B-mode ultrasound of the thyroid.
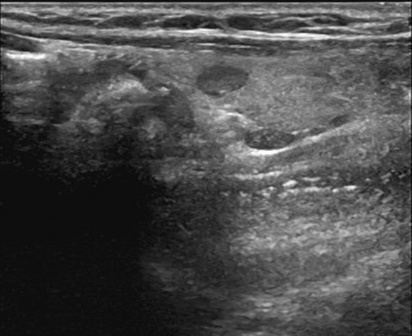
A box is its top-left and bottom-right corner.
Finding: A focal thyroid nodule is seen at (193, 59), (249, 99). Its width is about an eighth of the image's.
Biopsy outcome: benign.